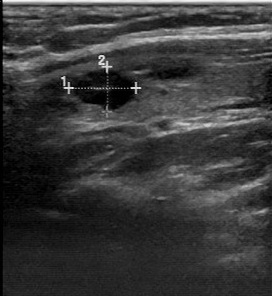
B-mode ultrasound of the thyroid.
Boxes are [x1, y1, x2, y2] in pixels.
A focal thyroid nodule is seen at [65, 68, 137, 111]. Biopsy result: benign.